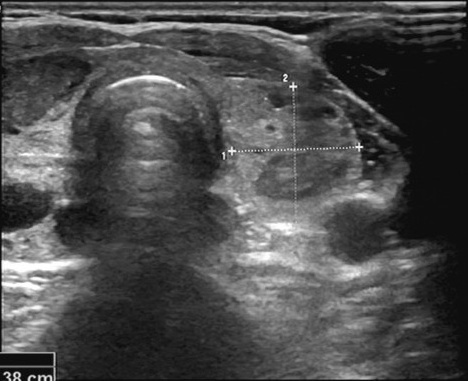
Grey-scale thyroid ultrasound image.
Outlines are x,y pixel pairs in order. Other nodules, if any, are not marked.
Ultrasound: There is a thyroid nodule at [272,92,252,105,233,129,229,146,234,166,242,181,267,199,302,203,320,198,353,170,359,152,356,128,344,105,333,98,297,90]. Its width is about a quarter of the image's.
Biopsy: benign.